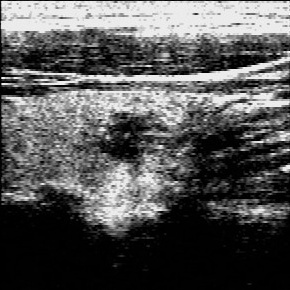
Grey-scale thyroid ultrasound image.
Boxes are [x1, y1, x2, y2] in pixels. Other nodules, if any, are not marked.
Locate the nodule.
[98, 108, 145, 164]
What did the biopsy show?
Cytology from needle biopsy was malignant.